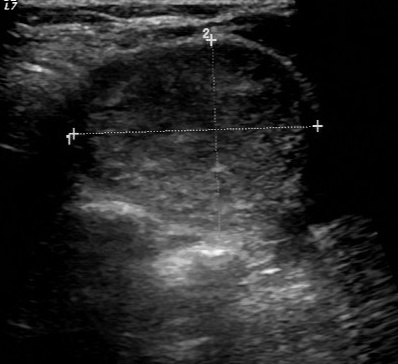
Thyroid sonogram, B-mode.
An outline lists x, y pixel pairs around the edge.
There is a thyroid nodule at [89, 64, 69, 97, 69, 128, 80, 158, 102, 182, 145, 208, 196, 228, 233, 231, 282, 210, 303, 185, 318, 111, 282, 59, 249, 43, 209, 37, 110, 53]. Cytology from needle biopsy was benign.